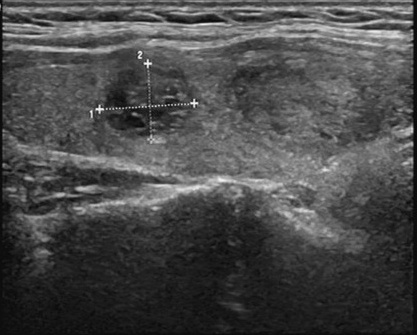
Still image from a thyroid ultrasound examination.
The image carries calipers.
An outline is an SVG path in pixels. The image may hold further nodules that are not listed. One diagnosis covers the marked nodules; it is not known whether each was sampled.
Finding: Two nodules are marked, from left to right: M126 49L110 60L103 74L94 106L96 119L106 129L120 136L135 139L168 137L189 115V82L180 65L157 50Z; M408 74L394 58L373 49L261 48L231 58L224 72L222 94L230 122L253 138L339 151L365 146L391 133L404 115L410 94Z.
Diagnosis on record: benign, recorded for the image as a whole.